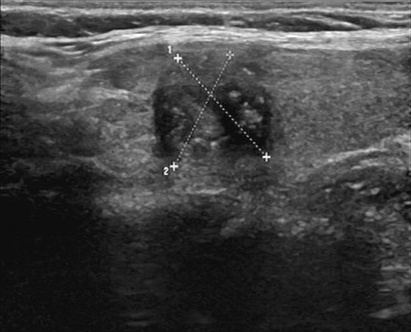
Neck ultrasound showing the thyroid, grey scale.
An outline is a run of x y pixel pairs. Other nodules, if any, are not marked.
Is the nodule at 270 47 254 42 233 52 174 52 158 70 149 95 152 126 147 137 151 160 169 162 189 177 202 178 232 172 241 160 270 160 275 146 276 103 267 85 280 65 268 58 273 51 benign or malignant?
Malignant.